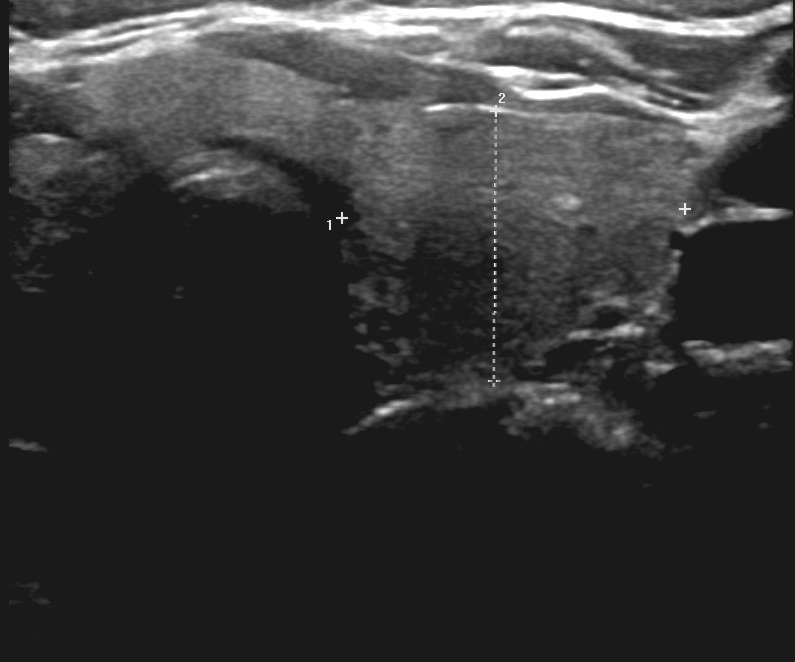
Still image from a thyroid ultrasound examination.
Calipers are visible.
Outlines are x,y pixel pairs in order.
nodule: [414,207,384,228,374,250,373,294,397,339,472,380,495,381,538,358,567,323,585,288,582,254,568,235,507,197,444,198]
biopsy: benign